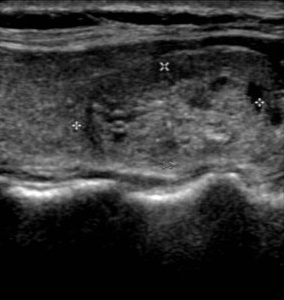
Neck ultrasound showing the thyroid, grey scale.
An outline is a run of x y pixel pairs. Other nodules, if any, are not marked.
Biopsy-proven benign nodule at 284 76 275 60 245 44 163 51 80 80 68 96 65 121 90 159 112 172 155 181 203 181 252 163 279 142 284 130.